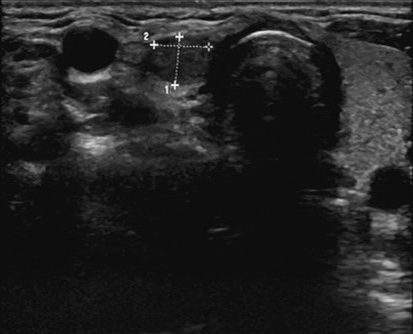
Grey-scale thyroid ultrasound image.
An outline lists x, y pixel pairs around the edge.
Ultrasound: A focal thyroid nodule is seen at [136, 59, 135, 65, 146, 70, 160, 82, 178, 88, 198, 85, 208, 71, 212, 54, 213, 35, 200, 33, 177, 35, 165, 33, 153, 39]. Its width is about a fifth of the image's.
Biopsy: malignant.